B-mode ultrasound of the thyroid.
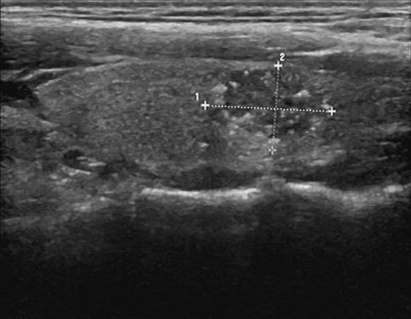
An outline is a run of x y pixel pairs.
A nodule is marked at 201 81 198 99 208 122 232 154 250 168 281 171 285 164 295 161 320 168 340 156 341 142 329 139 335 104 303 67 256 64 231 69 216 65. Cytology from needle biopsy was malignant.